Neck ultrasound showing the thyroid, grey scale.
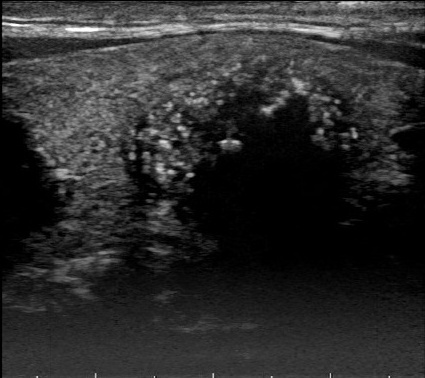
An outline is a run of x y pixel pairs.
Finding: A focal thyroid nodule is seen at 364 132 347 93 314 63 289 54 252 54 180 69 148 86 125 117 121 155 130 185 156 203 244 220 312 217 356 202 366 178.
Biopsy outcome: malignant.